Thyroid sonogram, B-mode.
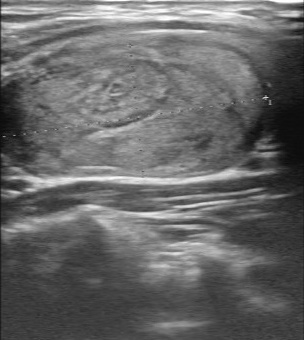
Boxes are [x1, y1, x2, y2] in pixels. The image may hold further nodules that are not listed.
{"nodules": [{"box": [0, 38, 268, 180]}], "biopsy": "benign"}